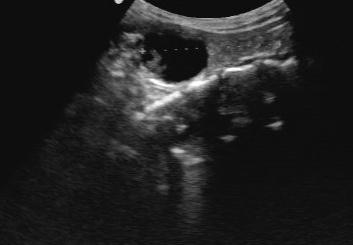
Neck ultrasound showing the thyroid, grey scale.
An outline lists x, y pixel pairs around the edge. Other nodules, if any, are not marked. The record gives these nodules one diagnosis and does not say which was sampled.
Ultrasound: A lobed area that may be several touching nodules is marked at [113, 38, 132, 69, 168, 85, 191, 78, 209, 66, 253, 56, 273, 56, 283, 44, 281, 36, 274, 32, 254, 38, 204, 38, 186, 34, 172, 26, 125, 29, 116, 32].
Diagnosis: benign, recorded for the image as a whole.